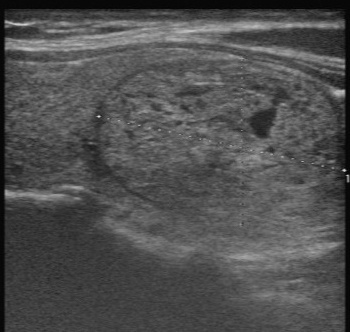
B-mode thyroid ultrasound.
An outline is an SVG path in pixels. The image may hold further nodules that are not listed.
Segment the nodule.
M104 92L99 118L104 171L124 194L147 206L220 221H292L331 196L338 166V118L316 86L296 73L235 57L163 56L137 65Z
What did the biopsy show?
Benign.